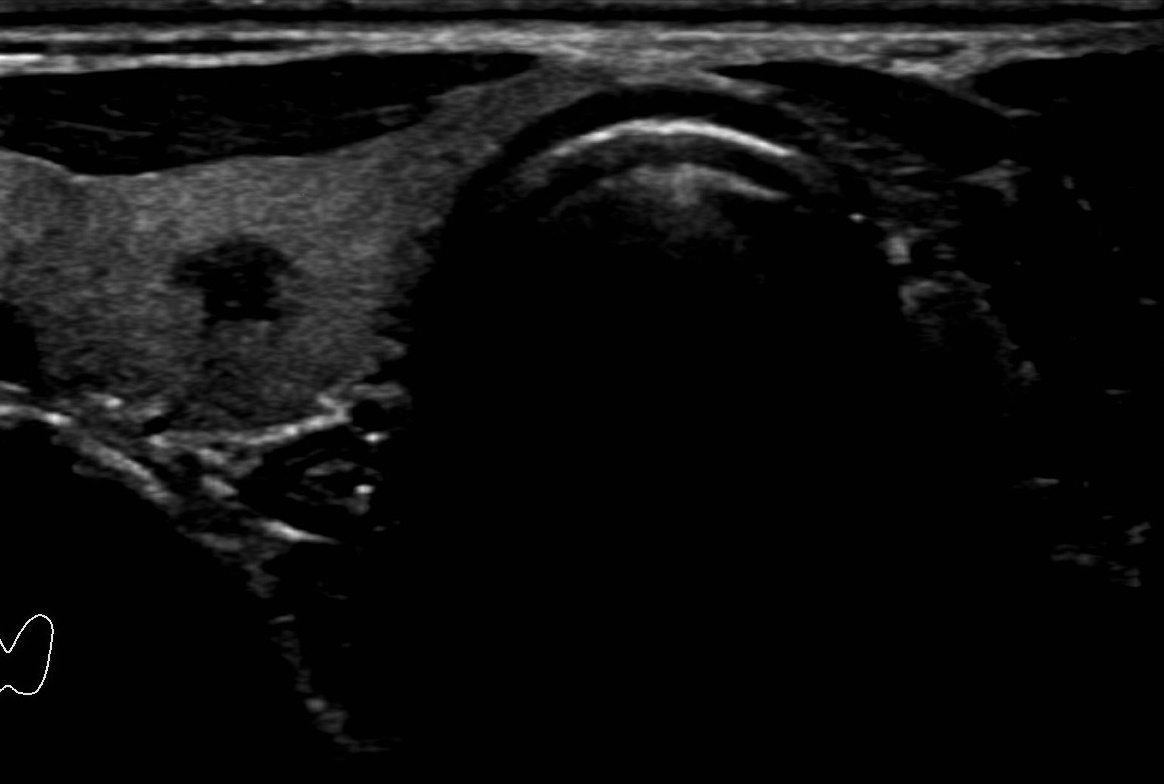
B-mode ultrasound of the thyroid.
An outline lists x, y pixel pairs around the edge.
The nodule is at [170, 250, 162, 276, 168, 288, 196, 297, 200, 315, 192, 331, 210, 337, 239, 322, 277, 324, 302, 273, 273, 244, 256, 239, 211, 237, 186, 242]. Its width is about an eighth of the image's. Malignant on needle biopsy.